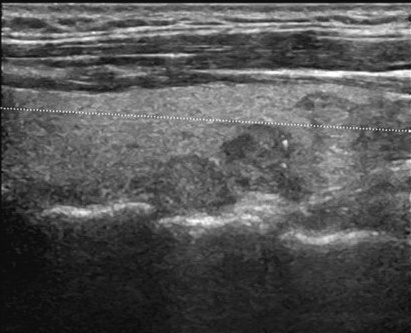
Still image from a thyroid ultrasound examination.
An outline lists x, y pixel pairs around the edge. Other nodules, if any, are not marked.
{"nodules": [{"outline": [312, 188, 306, 176, 293, 174, 296, 140, 279, 125, 259, 120, 238, 124, 213, 153, 191, 147, 176, 156, 165, 156, 155, 149, 121, 185, 117, 197, 173, 217, 211, 220, 231, 218, 236, 202, 253, 193, 267, 192, 303, 207]}], "biopsy": "benign"}